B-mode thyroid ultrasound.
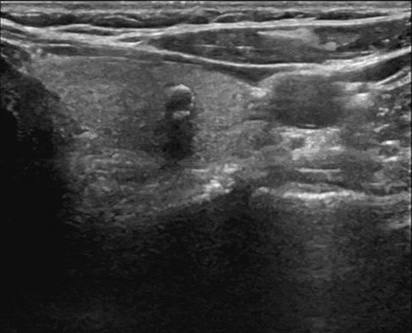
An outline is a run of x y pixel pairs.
A small thyroid nodule at 167 86 164 90 165 106 168 113 189 116 193 111 193 91 182 84 171 84, recorded as malignant.